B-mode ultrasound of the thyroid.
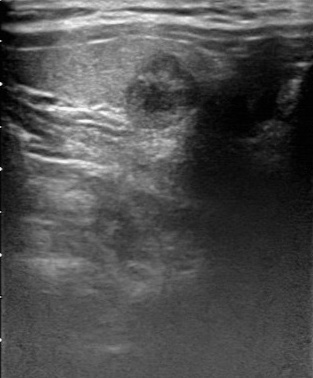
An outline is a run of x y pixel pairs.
Ultrasound: The nodule is at 160 45 146 47 133 54 133 67 119 90 122 108 136 129 163 131 179 127 192 118 202 101 198 83 184 58. Its width is about a quarter of the image's.
Biopsy: malignant.